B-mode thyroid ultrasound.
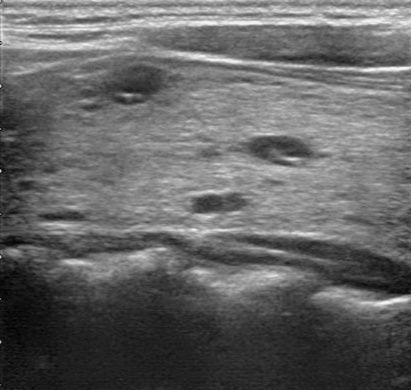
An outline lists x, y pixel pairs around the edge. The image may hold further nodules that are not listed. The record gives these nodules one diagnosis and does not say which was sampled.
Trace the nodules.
There are three marked nodules (left to right): [157, 69, 149, 64, 131, 64, 118, 67, 110, 77, 106, 86, 107, 95, 116, 105, 133, 105, 146, 100, 156, 89, 160, 80]; [243, 202, 239, 194, 207, 195, 199, 199, 193, 206, 200, 211, 237, 210]; [250, 139, 250, 148, 261, 158, 275, 163, 287, 165, 301, 163, 305, 161, 311, 152, 308, 145, 299, 137, 258, 135].
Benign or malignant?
One diagnosis is recorded for this image: benign.